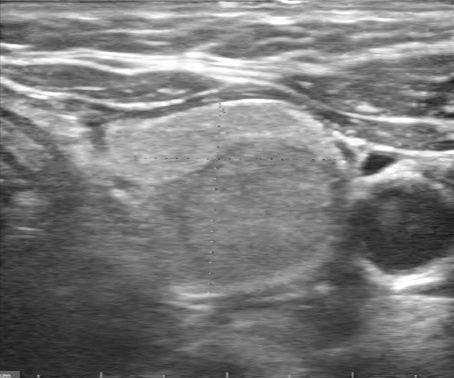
Neck ultrasound showing the thyroid, grey scale.
Calipers have been placed.
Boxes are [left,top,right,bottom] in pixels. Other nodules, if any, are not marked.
Location: [150,135,357,284]
Cytology: malignant